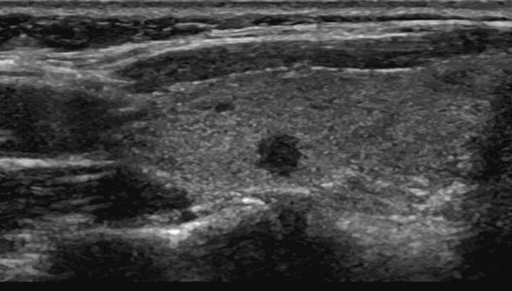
Still image from a thyroid ultrasound examination.
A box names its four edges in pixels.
nodule: left=253, top=132, right=305, bottom=180
biopsy: malignant